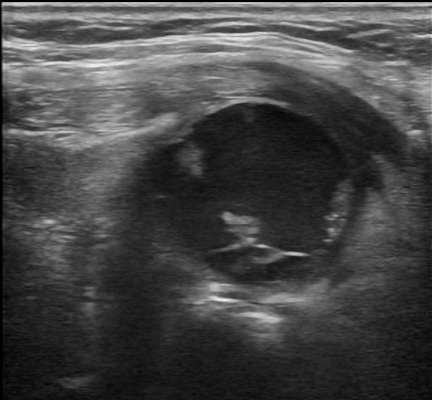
B-mode ultrasound of the thyroid.
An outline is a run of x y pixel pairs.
A nodule is marked at 190 123 166 144 157 173 163 217 174 242 204 271 250 288 300 288 322 279 349 232 353 195 344 149 335 136 306 114 268 103 228 104. Malignant on needle biopsy.